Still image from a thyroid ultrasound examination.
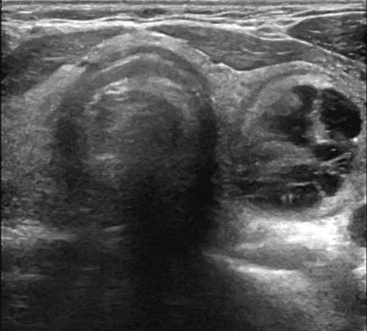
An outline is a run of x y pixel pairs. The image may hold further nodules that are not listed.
Findings: A nodule is marked at 269 73 254 82 229 114 229 158 240 204 269 221 316 223 366 205 367 92 313 68.
Cytology: malignant.